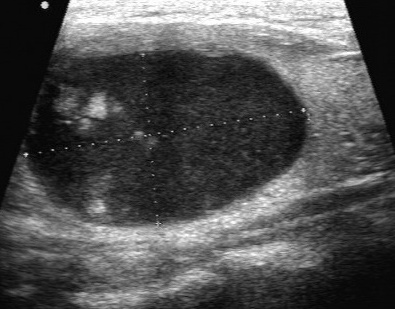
Neck ultrasound showing the thyroid, grey scale.
Calipers are visible.
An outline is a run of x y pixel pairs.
A thyroid nodule, benign on biopsy, at 28 165 60 212 105 227 172 228 272 188 307 149 305 100 281 66 263 56 71 54 53 67 35 105.